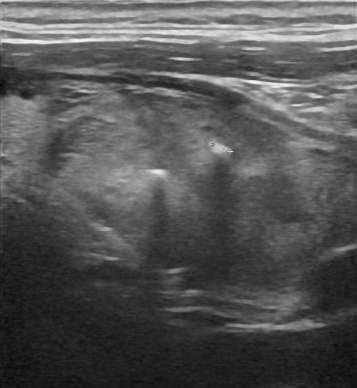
Grey-scale thyroid ultrasound image.
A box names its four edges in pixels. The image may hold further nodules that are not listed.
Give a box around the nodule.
left=39, top=74, right=357, bottom=291
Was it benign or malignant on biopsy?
Benign.